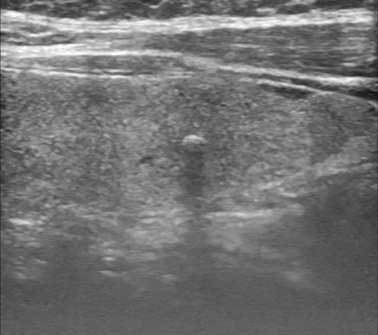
B-mode thyroid ultrasound.
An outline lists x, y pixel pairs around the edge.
A small thyroid nodule at [182, 140, 182, 150, 190, 155, 199, 156, 206, 154, 209, 151, 209, 141, 206, 134, 204, 133, 189, 134], recorded as benign.